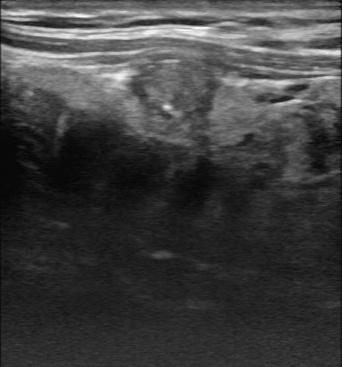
Grey-scale thyroid ultrasound image.
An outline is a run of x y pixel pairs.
Biopsy-proven malignant nodule at 131 54 123 79 123 97 136 99 144 131 149 135 183 141 196 156 221 164 224 154 220 144 220 123 209 118 226 77 231 71 241 71 240 67 217 56 175 46 152 46.